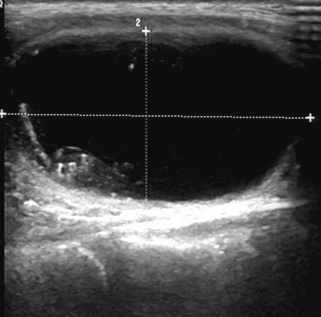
Grey-scale thyroid ultrasound image.
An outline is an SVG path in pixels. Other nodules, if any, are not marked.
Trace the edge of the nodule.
M0 93L3 133L37 177L115 201L248 195L304 141L303 76L279 43L247 31L120 24L36 40L10 68Z
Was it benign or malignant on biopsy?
Benign.